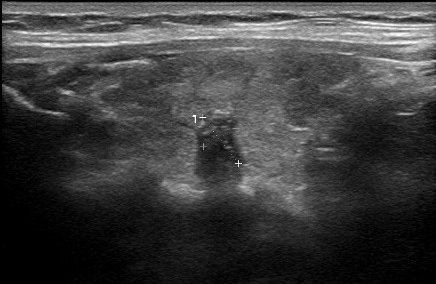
Still image from a thyroid ultrasound examination.
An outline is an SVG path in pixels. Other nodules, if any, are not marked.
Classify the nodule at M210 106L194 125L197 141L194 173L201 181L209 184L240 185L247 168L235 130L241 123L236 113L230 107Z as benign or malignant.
Malignant.